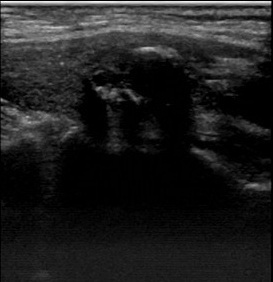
B-mode ultrasound of the thyroid.
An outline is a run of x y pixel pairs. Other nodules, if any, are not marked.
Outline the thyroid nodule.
78 60 75 77 79 91 94 108 112 117 146 126 183 124 194 115 196 105 186 66 181 55 168 44 156 41 114 43 91 49
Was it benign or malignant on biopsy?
Malignant.